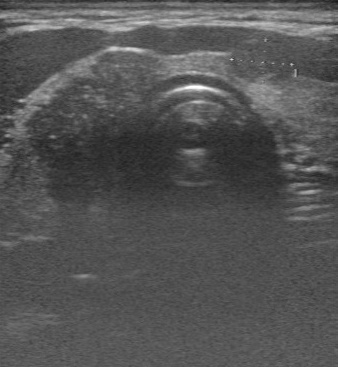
B-mode thyroid ultrasound.
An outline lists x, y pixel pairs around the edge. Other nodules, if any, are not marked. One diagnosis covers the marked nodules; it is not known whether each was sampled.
{"nodules": [{"outline": [154, 49, 113, 45, 30, 103, 23, 122, 28, 152, 43, 192, 65, 219, 82, 217, 96, 209, 114, 212, 122, 206, 125, 133, 155, 111, 161, 79, 172, 71]}, {"outline": [235, 44, 232, 54, 232, 70, 237, 78, 247, 83, 262, 87, 283, 86, 293, 78, 298, 64, 296, 52, 291, 44, 282, 35, 273, 32, 262, 32, 246, 37]}], "recorded_diagnosis": "malignant"}